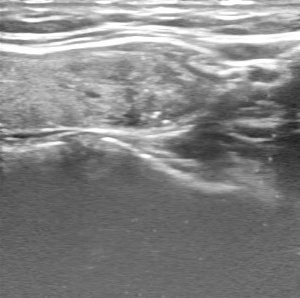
B-mode thyroid ultrasound.
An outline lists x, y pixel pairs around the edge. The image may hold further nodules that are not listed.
{"nodules": [{"outline": [57, 72, 57, 85, 71, 96, 85, 113, 119, 129, 156, 128, 188, 120, 212, 102, 215, 90, 206, 80, 191, 77, 160, 60, 144, 57, 67, 62]}], "biopsy": "benign"}